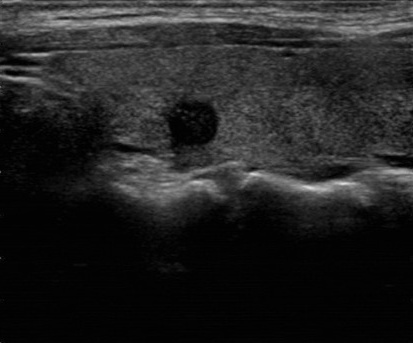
Thyroid sonogram, B-mode.
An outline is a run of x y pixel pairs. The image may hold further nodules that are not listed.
Ultrasound: There is a thyroid nodule at 165 108 163 120 168 130 170 139 181 145 207 142 217 133 219 126 218 115 216 109 209 100 179 97 170 102.
Biopsy: malignant.